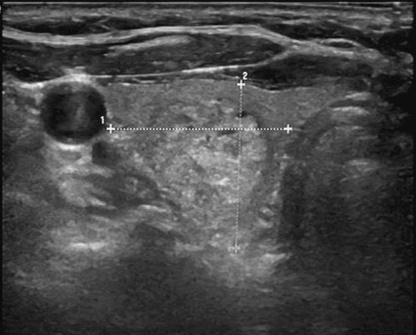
Neck ultrasound showing the thyroid, grey scale.
Calipers are visible.
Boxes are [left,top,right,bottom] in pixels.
There is a thyroid nodule at [142,97,273,205]. Needle biopsy: benign.